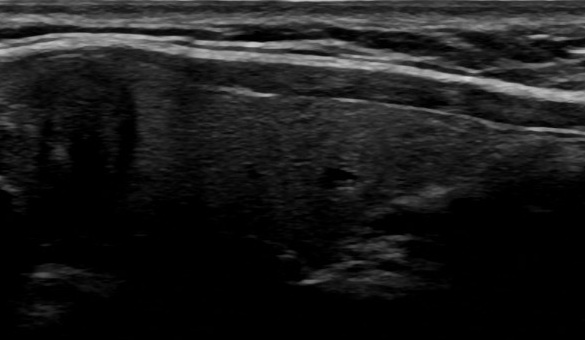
Thyroid sonogram, B-mode.
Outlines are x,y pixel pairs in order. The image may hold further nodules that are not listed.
Findings: There is a thyroid nodule at [314,180,319,187,334,190,351,188,360,183,359,175,350,171,333,168,326,162,324,162,319,168].
Recorded diagnosis: malignant.